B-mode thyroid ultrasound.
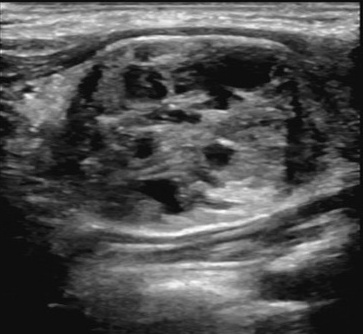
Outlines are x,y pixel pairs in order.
Biopsy-proven benign nodule at [332,75,285,41,245,32,141,35,110,44,50,79,40,157,44,182,71,207,126,224,173,221,286,194,326,170,336,131].